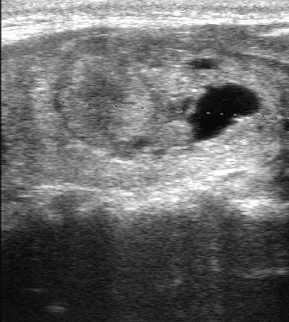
B-mode ultrasound of the thyroid.
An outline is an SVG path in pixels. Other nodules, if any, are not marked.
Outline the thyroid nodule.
M49 76L53 116L69 137L95 147L141 153L207 150L246 141L274 128L277 89L269 71L250 57L98 43L74 48Z
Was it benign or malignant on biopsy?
Benign on needle biopsy.